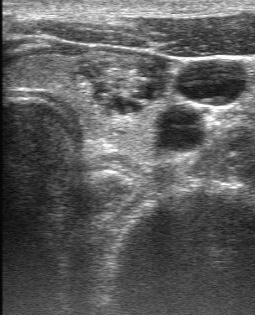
B-mode thyroid ultrasound.
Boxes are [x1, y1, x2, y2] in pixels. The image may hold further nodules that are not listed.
{"nodules": [{"box": [72, 44, 178, 118]}], "biopsy": "benign"}